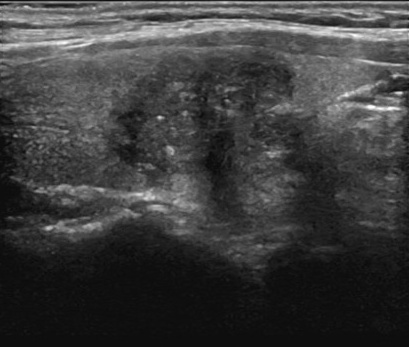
B-mode ultrasound of the thyroid.
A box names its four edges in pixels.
A nodule is marked at left=101, top=47, right=291, bottom=169. Needle biopsy: malignant.